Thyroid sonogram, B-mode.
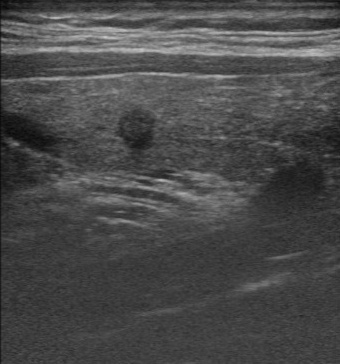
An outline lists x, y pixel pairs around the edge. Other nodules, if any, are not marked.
Thyroid nodule: [144, 111, 134, 112, 122, 116, 116, 134, 122, 146, 131, 150, 145, 149, 151, 146, 154, 121, 151, 115]. The diagnosis on record is malignant.